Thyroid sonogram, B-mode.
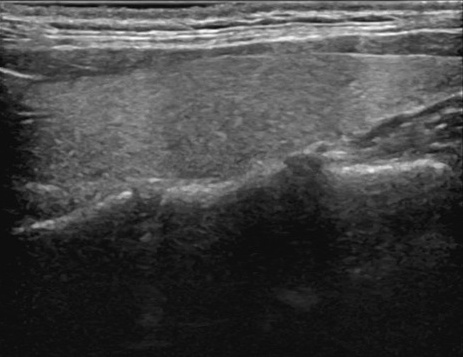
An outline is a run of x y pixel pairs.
Nodule: 15 197 15 202 18 207 27 214 51 218 67 213 76 205 75 196 66 188 60 185 47 182 27 182 20 186
Biopsy result: malignant